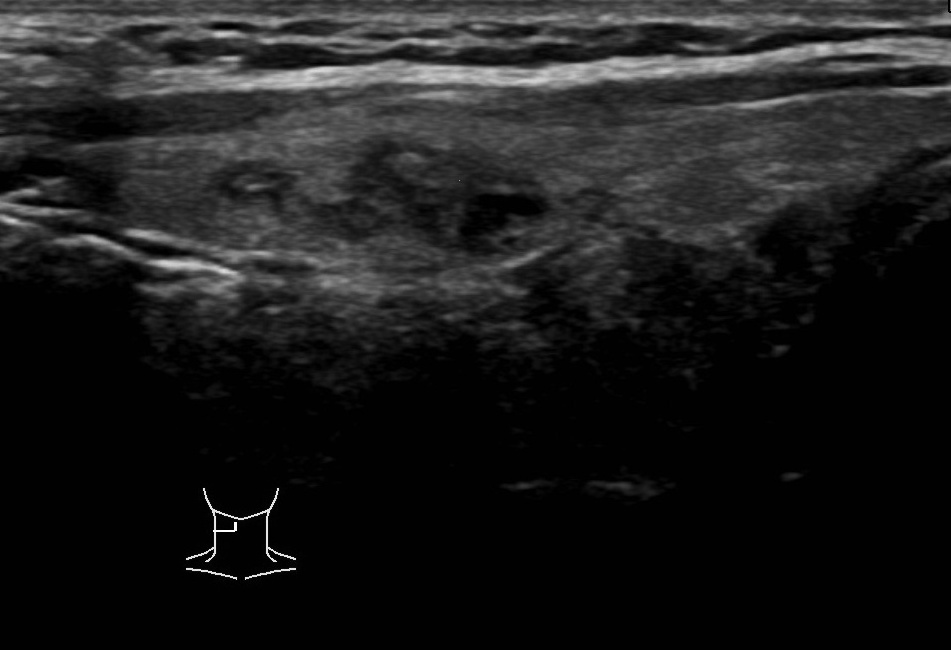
Still image from a thyroid ultrasound examination.
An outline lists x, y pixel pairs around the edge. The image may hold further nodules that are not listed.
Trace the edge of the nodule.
[206, 179, 214, 196, 280, 227, 270, 240, 288, 254, 408, 289, 443, 273, 523, 258, 546, 239, 558, 212, 542, 183, 489, 148, 445, 146, 387, 127, 322, 148, 245, 148]
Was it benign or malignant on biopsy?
Benign.